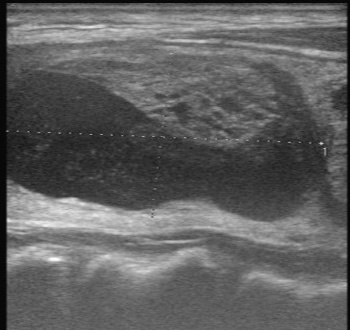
Thyroid sonogram, B-mode.
Calipers are visible.
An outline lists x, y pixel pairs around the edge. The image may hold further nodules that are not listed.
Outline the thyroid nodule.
[9, 91, 9, 165, 29, 194, 281, 222, 302, 211, 320, 181, 322, 138, 307, 93, 284, 69, 257, 58, 79, 49, 34, 58]
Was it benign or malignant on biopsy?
Cytology from needle biopsy was benign.